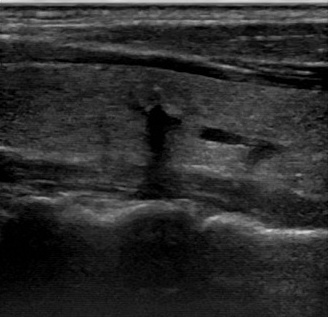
B-mode thyroid ultrasound.
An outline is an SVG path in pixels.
A nodule is marked at M125 96V104L131 112L149 122L167 125L177 124L197 111V98L191 84L185 79L179 77H148L132 84Z. It was benign on biopsy.